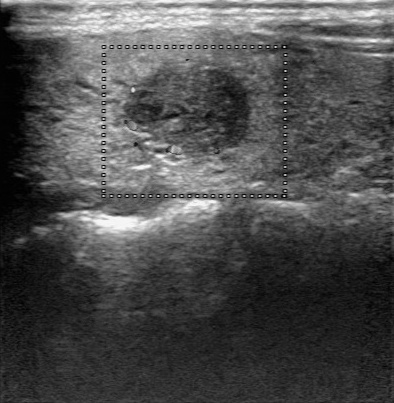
Ultrasound image of the thyroid gland.
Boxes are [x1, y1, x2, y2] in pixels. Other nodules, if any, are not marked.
{"nodules": [{"box": [111, 54, 252, 177]}], "biopsy": "malignant"}